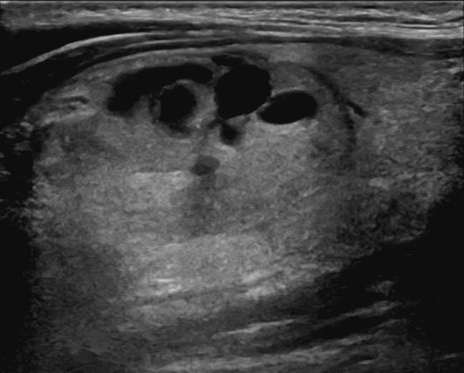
B-mode ultrasound of the thyroid.
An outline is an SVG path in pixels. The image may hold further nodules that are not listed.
nodule: M330 87L252 47L124 70L110 80L102 105L103 166L117 206L147 231L194 235L257 223L299 204L336 180L346 159V120Z
biopsy: benign